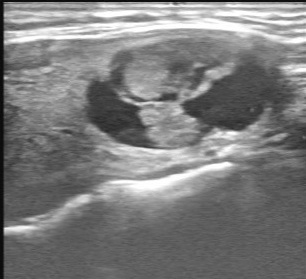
B-mode ultrasound of the thyroid.
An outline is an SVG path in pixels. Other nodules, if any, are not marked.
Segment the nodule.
M297 93L263 54L229 40L187 35L118 47L108 58L104 75L84 83L80 108L108 141L154 152L194 147L223 131L238 132L257 122L262 110L292 106Z
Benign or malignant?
Needle biopsy: benign.